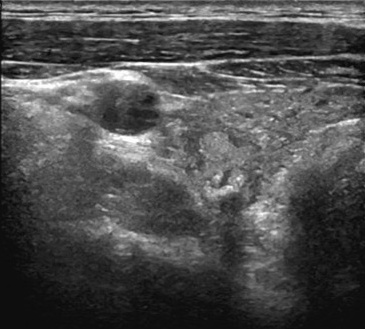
Neck ultrasound showing the thyroid, grey scale.
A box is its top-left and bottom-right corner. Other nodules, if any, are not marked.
Findings: Thyroid nodule: (185, 133), (256, 203).
Cytology: benign.